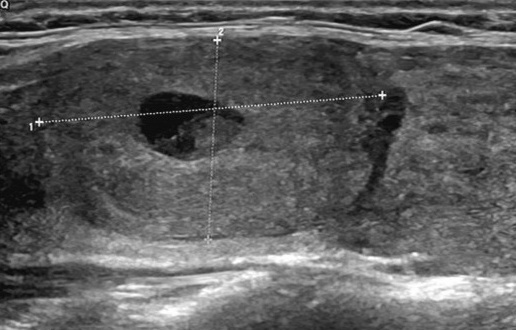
Thyroid sonogram, B-mode.
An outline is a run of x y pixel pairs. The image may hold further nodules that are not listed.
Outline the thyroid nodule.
30 105 31 133 80 225 107 237 197 242 314 231 367 187 378 151 377 79 346 47 319 38 79 43 49 65
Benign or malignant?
Benign.